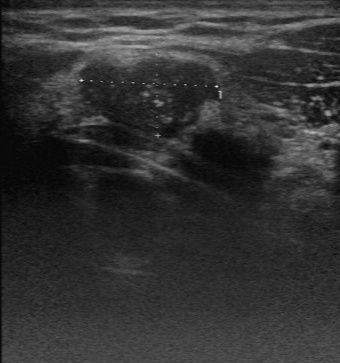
Still image from a thyroid ultrasound examination.
The image carries calipers.
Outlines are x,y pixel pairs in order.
A focal thyroid nodule is seen at [220,93,214,70,199,62,167,59,157,54,93,60,75,71,77,92,86,109,115,124,153,136,171,135,196,123,201,107,207,102,218,101]. It spans about two fifths of the image width. Malignant on needle biopsy.